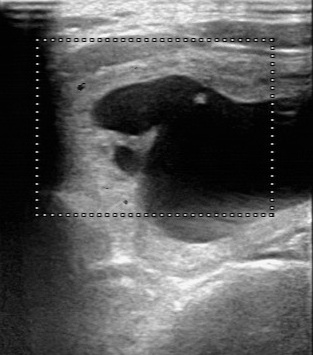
Ultrasound image of the thyroid gland.
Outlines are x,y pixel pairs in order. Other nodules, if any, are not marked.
Biopsy-proven benign nodule at [93,105,92,119,106,131,156,131,138,177,137,208,143,223,187,244,236,236,313,197,313,86,282,96,238,98,193,75,163,72,124,82]. It spans about two thirds of the image width.